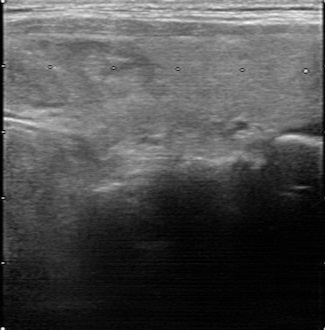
Thyroid sonogram, B-mode.
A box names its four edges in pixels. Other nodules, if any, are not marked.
Thyroid nodule: left=6, top=41, right=150, bottom=105. Its width is about two fifths of the image's. Biopsy result: benign.